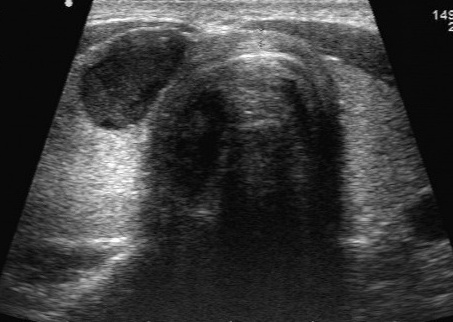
B-mode ultrasound of the thyroid.
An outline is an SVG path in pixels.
Nodule: M182 38L162 25L123 22L91 38L82 47L76 66V100L86 121L102 126H119L136 118L185 61L187 47Z
Biopsy result: benign